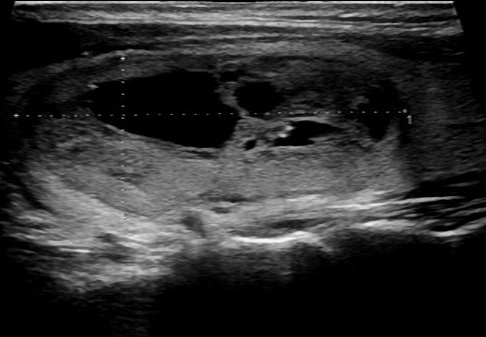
B-mode ultrasound of the thyroid.
Calipers are visible.
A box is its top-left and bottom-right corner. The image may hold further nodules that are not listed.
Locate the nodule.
(12, 54), (408, 219)
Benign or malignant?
Cytology from needle biopsy was benign.